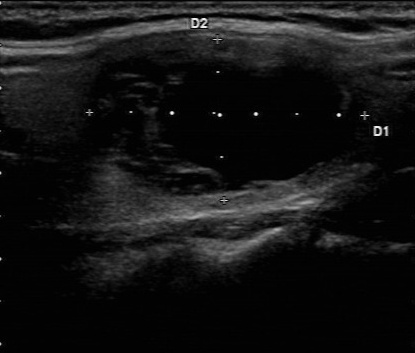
Neck ultrasound showing the thyroid, grey scale.
Calipers are visible.
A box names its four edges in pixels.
Thyroid nodule: left=83, top=31, right=369, bottom=207. Cytology from needle biopsy was benign.